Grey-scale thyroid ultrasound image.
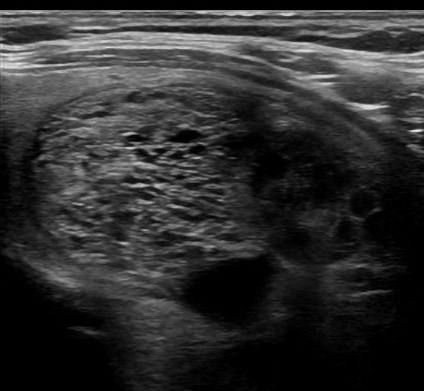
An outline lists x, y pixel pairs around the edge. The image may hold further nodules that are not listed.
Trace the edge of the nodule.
[36, 110, 15, 191, 41, 248, 64, 264, 169, 299, 218, 262, 273, 250, 311, 271, 348, 261, 406, 264, 409, 174, 356, 130, 288, 96, 212, 77, 95, 86]
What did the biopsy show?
Needle biopsy: benign.